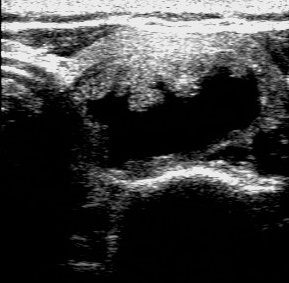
B-mode ultrasound of the thyroid.
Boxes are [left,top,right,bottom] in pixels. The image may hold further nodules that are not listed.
A nodule is marked at [74,54,259,178]. It was benign on biopsy.